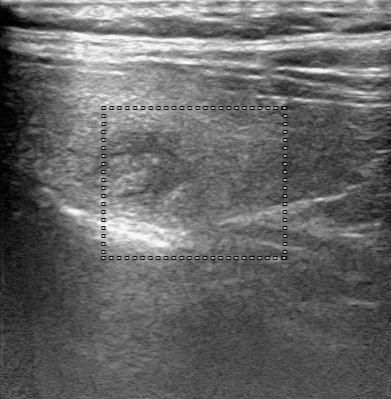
Ultrasound image of the thyroid gland.
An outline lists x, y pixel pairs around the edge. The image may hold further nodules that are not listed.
{"nodules": [{"outline": [103, 135, 94, 155, 90, 184, 92, 190, 108, 204, 150, 222, 181, 222, 194, 217, 200, 211, 204, 202, 204, 191, 197, 154, 192, 143, 181, 132, 115, 130]}], "biopsy": "benign"}